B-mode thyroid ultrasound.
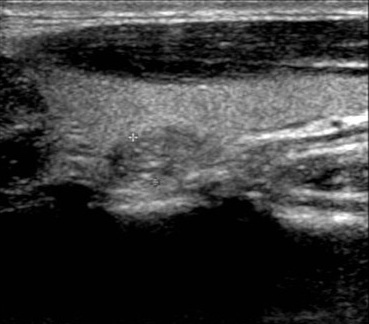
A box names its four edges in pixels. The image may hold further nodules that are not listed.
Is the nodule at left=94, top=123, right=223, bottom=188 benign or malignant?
Needle biopsy: benign.